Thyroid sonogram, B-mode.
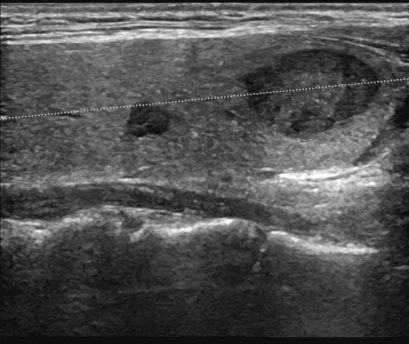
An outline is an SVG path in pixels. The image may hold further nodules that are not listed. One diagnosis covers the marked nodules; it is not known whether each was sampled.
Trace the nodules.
There are two marked nodules (left to right): M124 116L134 136H153L172 129L171 114L142 97L129 104Z; M384 78L375 66L360 57L333 47L284 52L264 67L245 76L243 91L247 104L263 123L278 132L305 137L327 130L336 121L347 120L361 111L384 87Z.
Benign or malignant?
One diagnosis is recorded for this image: malignant.